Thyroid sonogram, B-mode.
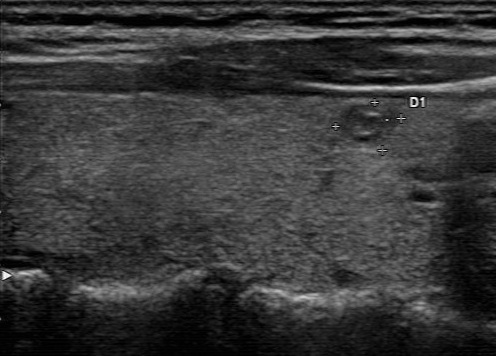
The image carries calipers.
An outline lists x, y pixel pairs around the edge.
Nodule: [337, 116, 335, 131, 345, 143, 357, 149, 378, 151, 391, 146, 397, 136, 402, 120, 398, 111, 381, 102, 373, 100, 361, 100, 347, 105]
Biopsy result: benign